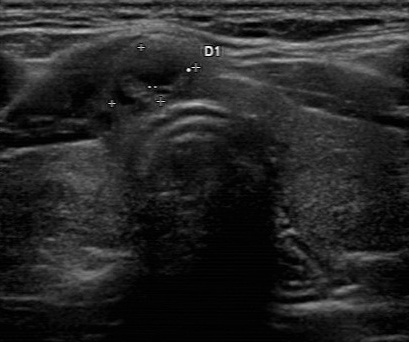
Still image from a thyroid ultrasound examination.
The image carries calipers.
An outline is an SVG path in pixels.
Benign nodule (needle biopsy): M201 43L137 33L113 37L60 57L1 113L0 153L9 148L99 140L189 97L204 58Z.